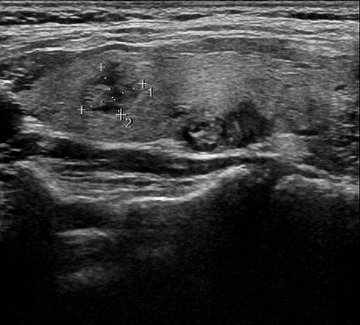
Thyroid sonogram, B-mode.
Calipers are visible.
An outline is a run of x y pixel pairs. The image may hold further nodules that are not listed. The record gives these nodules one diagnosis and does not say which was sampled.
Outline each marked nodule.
There are two marked nodules (left to right): 102 64 93 69 84 81 81 91 82 106 94 115 103 117 122 117 130 113 140 104 144 96 142 79 131 67 119 64; 277 127 275 117 264 114 255 101 248 98 208 109 189 102 175 102 167 107 161 117 163 127 171 138 179 144 199 152 214 152 258 143 272 137.
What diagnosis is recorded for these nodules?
One diagnosis is recorded for this image: benign.